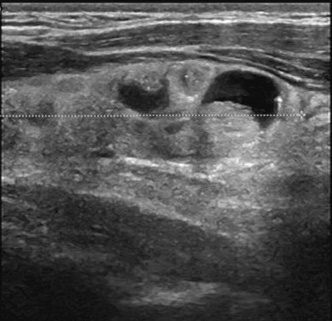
B-mode ultrasound of the thyroid.
Calipers have been placed.
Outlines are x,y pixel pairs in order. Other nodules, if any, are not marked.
Thyroid nodule: [97,101,99,124,109,140,147,153,182,157,250,156,293,132,301,118,300,88,286,77,249,63,158,58,129,64,106,79]. Cytology from needle biopsy was benign.